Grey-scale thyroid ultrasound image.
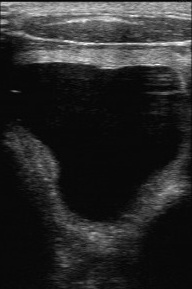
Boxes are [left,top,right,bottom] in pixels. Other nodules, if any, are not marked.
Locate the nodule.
[12,59,181,229]
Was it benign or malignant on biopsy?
Needle biopsy: benign.